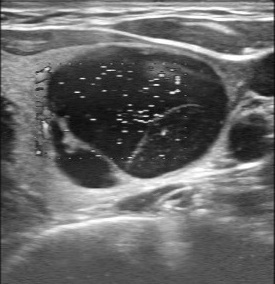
Grey-scale thyroid ultrasound image.
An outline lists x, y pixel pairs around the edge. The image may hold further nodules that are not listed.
{"nodules": [{"outline": [44, 82, 43, 107, 55, 160, 72, 183, 86, 188, 137, 187, 176, 172, 217, 146, 230, 112, 229, 95, 216, 64, 187, 54, 83, 48, 64, 57]}], "biopsy": "benign"}